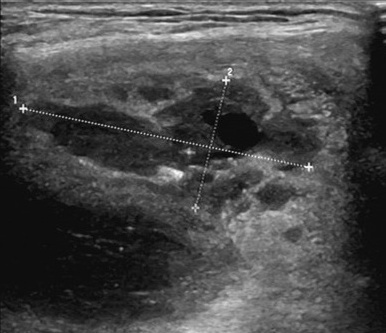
Still image from a thyroid ultrasound examination.
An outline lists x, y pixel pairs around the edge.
A focal thyroid nodule is seen at [19, 110, 26, 133, 127, 175, 171, 204, 223, 217, 283, 207, 312, 178, 321, 155, 316, 132, 275, 93, 243, 78, 82, 75, 46, 87]. Benign on needle biopsy.